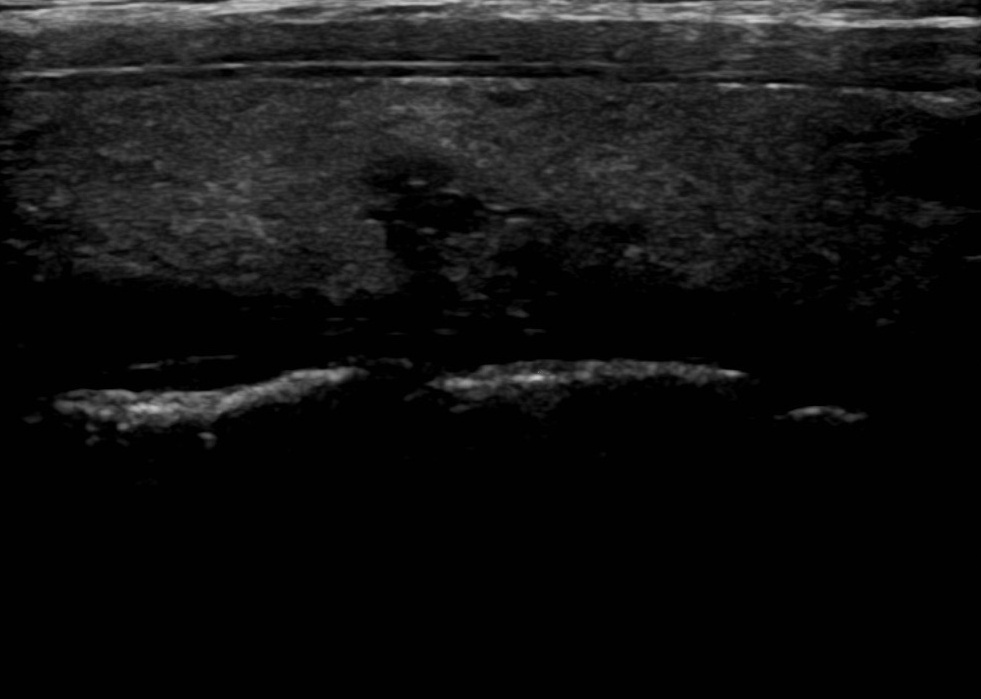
B-mode ultrasound of the thyroid.
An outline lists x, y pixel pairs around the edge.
A focal thyroid nodule is seen at [357, 164, 358, 181, 377, 197, 354, 208, 377, 229, 398, 295, 467, 310, 533, 337, 556, 333, 578, 276, 676, 284, 690, 275, 659, 246, 644, 211, 626, 208, 614, 220, 577, 222, 489, 187, 454, 164, 383, 155]. Malignant on needle biopsy.